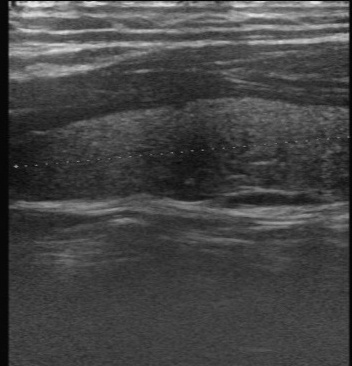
Grey-scale thyroid ultrasound image.
Calipers have been placed.
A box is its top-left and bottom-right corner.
A nodule is marked at (145, 130), (216, 198). Its width is about a fifth of the image's. Biopsy result: benign.